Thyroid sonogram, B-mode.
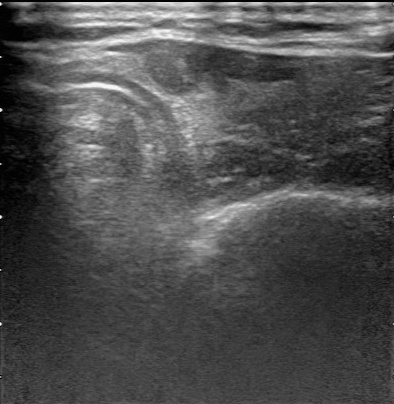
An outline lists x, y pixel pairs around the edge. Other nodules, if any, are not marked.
There is a thyroid nodule at [142, 59, 144, 65, 151, 79, 160, 90, 165, 92, 179, 92, 184, 89, 187, 78, 189, 63, 188, 60, 172, 52, 166, 51, 147, 53]. The diagnosis on record is malignant.